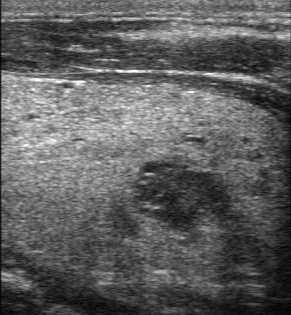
B-mode thyroid ultrasound.
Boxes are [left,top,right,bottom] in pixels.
The nodule is at [134,155,233,234]. Benign on needle biopsy.